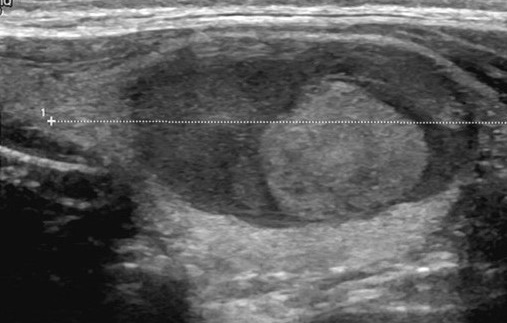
Thyroid sonogram, B-mode.
The image carries calipers.
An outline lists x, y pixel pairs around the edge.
Thyroid nodule: [112, 91, 115, 109, 126, 116, 132, 163, 170, 200, 271, 232, 378, 221, 404, 203, 448, 195, 481, 167, 499, 106, 438, 58, 363, 35, 191, 41, 126, 66]. Needle biopsy: benign.